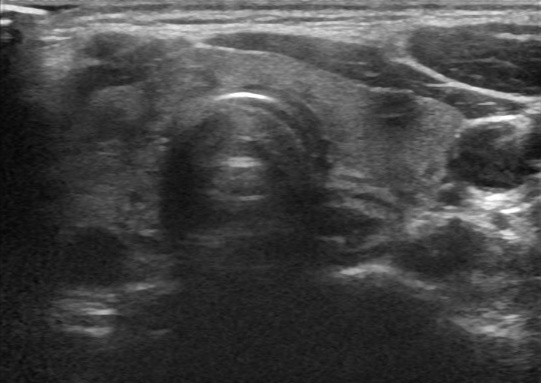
Neck ultrasound showing the thyroid, grey scale.
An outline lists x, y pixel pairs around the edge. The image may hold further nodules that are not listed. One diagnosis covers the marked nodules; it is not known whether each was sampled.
{"nodules": [{"outline": [91, 93, 89, 100, 94, 111, 104, 119, 115, 125, 142, 124, 145, 123, 149, 115, 150, 98, 141, 87, 130, 81, 111, 81, 99, 84]}, {"outline": [365, 101, 362, 113, 366, 123, 377, 128, 388, 136, 409, 137, 418, 131, 420, 112, 412, 98, 399, 95, 383, 94, 372, 97]}], "recorded_diagnosis": "benign"}